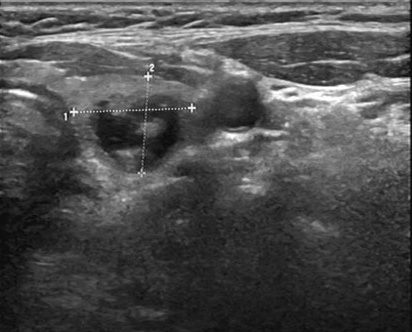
Neck ultrasound showing the thyroid, grey scale.
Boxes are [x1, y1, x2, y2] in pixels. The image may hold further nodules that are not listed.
{"nodules": [{"box": [82, 86, 184, 176]}], "biopsy": "benign"}